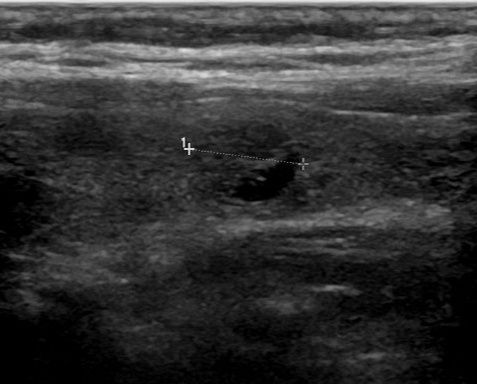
Thyroid sonogram, B-mode.
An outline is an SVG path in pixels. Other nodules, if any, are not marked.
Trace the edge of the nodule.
M294 134L265 121L218 122L200 131L191 154L195 181L208 194L236 207H255L270 201L290 189L306 161L305 151Z
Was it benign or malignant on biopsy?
Benign.